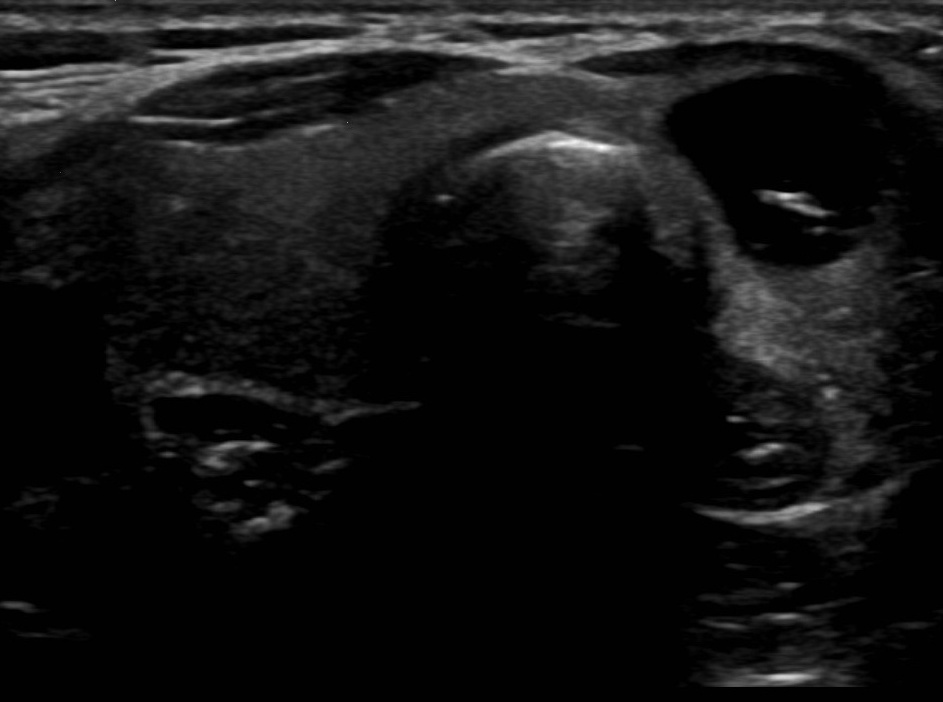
B-mode thyroid ultrasound.
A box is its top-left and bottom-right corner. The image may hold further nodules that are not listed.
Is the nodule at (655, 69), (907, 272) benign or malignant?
Benign.